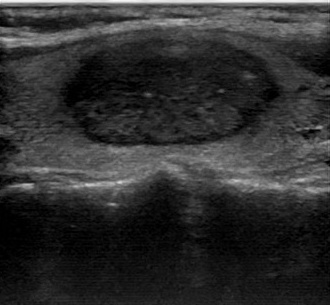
B-mode ultrasound of the thyroid.
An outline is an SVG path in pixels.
Ultrasound: Thyroid nodule: M56 86L57 100L81 137L122 149L209 147L243 135L260 136L265 117L288 95L277 71L232 41L210 36H141L73 55Z.
Biopsy: malignant.